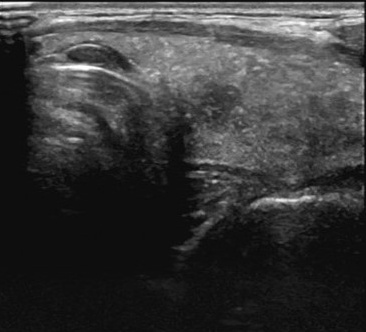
Thyroid sonogram, B-mode.
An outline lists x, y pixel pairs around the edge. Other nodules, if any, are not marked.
{"nodules": [{"outline": [49, 52, 61, 56, 66, 64, 84, 65, 107, 71, 134, 72, 136, 66, 119, 47, 105, 39, 96, 37, 78, 38, 65, 43]}], "biopsy": "malignant"}